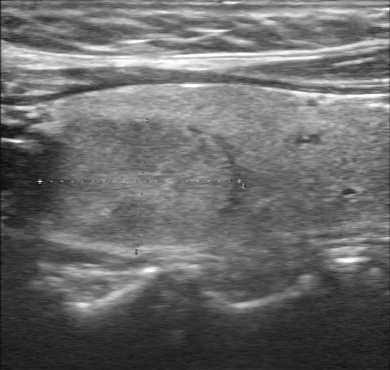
B-mode thyroid ultrasound.
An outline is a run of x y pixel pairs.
Ultrasound: A nodule is marked at 27 192 31 222 66 237 127 249 192 247 235 229 260 178 231 135 207 123 172 120 157 113 83 110 64 114. Its width is about three fifths of the image's.
Biopsy: malignant.